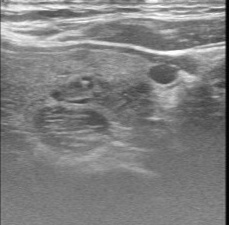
Still image from a thyroid ultrasound examination.
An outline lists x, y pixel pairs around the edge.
Thyroid nodule: [93, 74, 77, 74, 64, 78, 53, 86, 36, 109, 36, 134, 65, 159, 86, 157, 106, 144, 107, 116, 101, 87]. It spans about a third of the image width. Needle biopsy: benign.